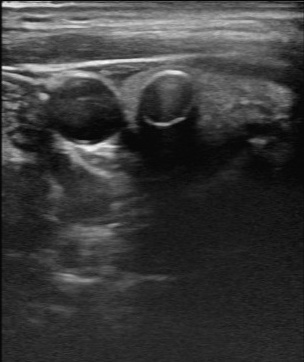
Thyroid sonogram, B-mode.
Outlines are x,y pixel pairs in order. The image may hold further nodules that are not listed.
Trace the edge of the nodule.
[186,71,176,67,165,68,143,80,137,93,138,118,149,125,165,125,178,121,191,109,195,93,194,83]
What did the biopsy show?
Biopsy result: malignant.